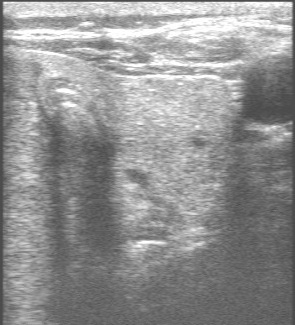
B-mode ultrasound of the thyroid.
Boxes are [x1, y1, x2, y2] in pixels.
There is a thyroid nodule at [35, 69, 110, 142]. Cytology from needle biopsy was benign.